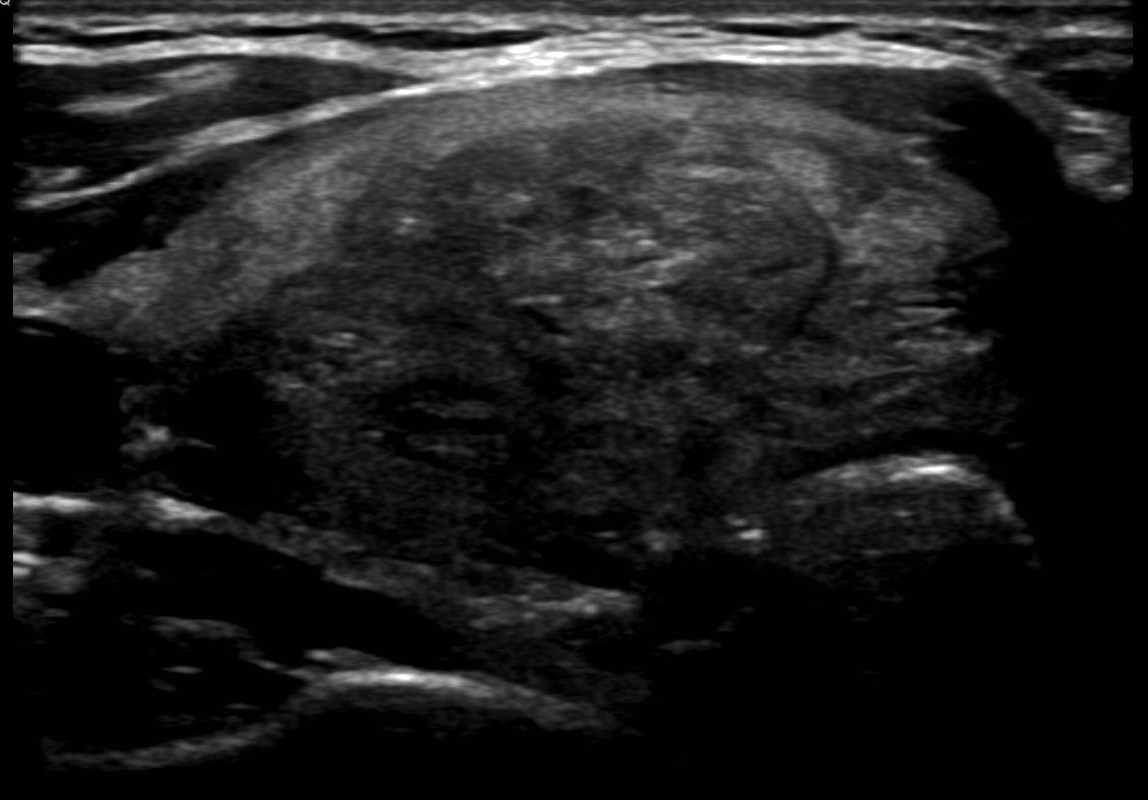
Still image from a thyroid ultrasound examination.
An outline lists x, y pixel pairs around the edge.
A focal thyroid nodule is seen at [944, 201, 816, 134, 651, 105, 435, 152, 402, 128, 337, 222, 218, 325, 107, 343, 114, 444, 90, 495, 347, 542, 365, 571, 426, 565, 467, 598, 637, 586, 632, 561, 881, 460, 901, 346, 853, 240, 874, 205]. It was benign on biopsy.